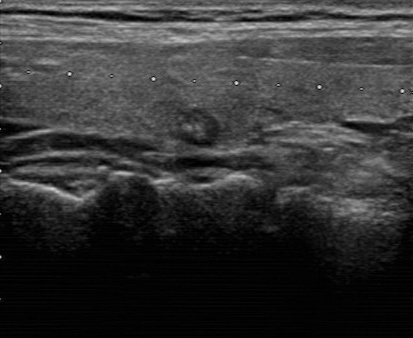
Still image from a thyroid ultrasound examination.
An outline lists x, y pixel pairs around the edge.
Benign nodule: [182, 113, 174, 130, 179, 139, 194, 145, 207, 145, 215, 139, 218, 132, 215, 119, 199, 111, 188, 111].